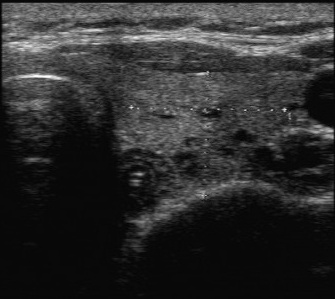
B-mode thyroid ultrasound.
Calipers have been placed.
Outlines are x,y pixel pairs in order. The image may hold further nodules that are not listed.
A nodule is marked at [127,113,134,144,153,173,177,189,205,192,246,178,277,155,290,129,293,111,283,93,248,72,183,69,152,75,135,93]. Its width is about half of the image's. It was benign on biopsy.